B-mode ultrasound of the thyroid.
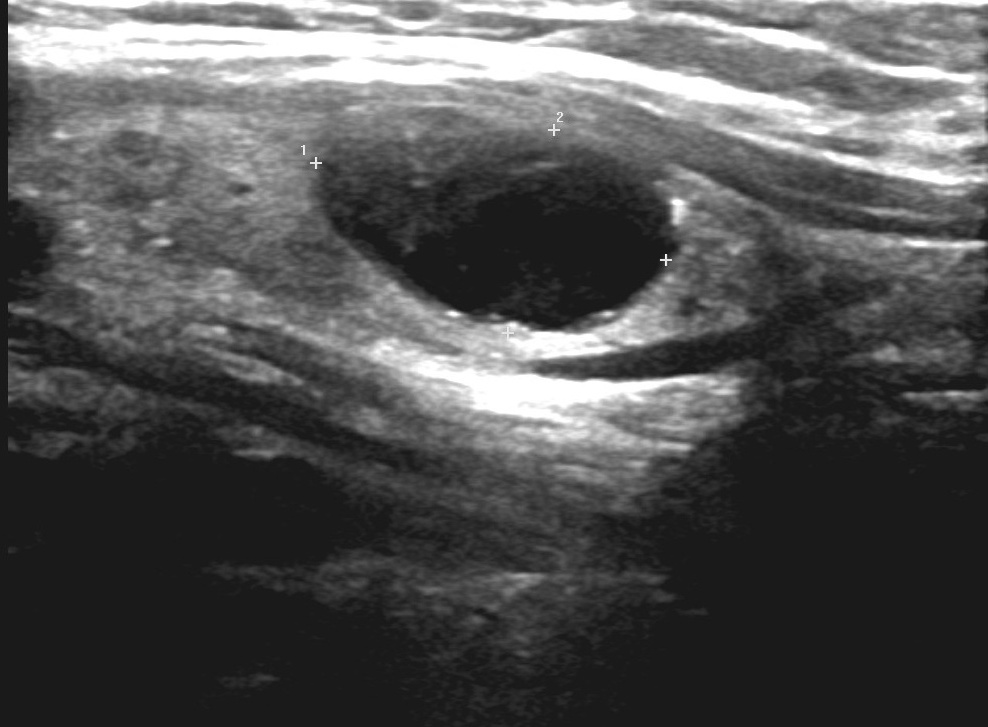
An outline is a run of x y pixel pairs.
Malignant nodule (needle biopsy): 322 135 314 199 335 245 390 289 470 326 542 335 594 329 660 295 679 261 681 185 633 142 395 99 355 109.